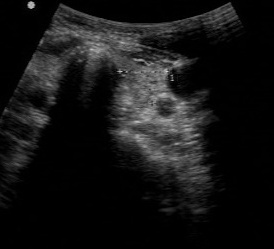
B-mode ultrasound of the thyroid.
The image carries calipers.
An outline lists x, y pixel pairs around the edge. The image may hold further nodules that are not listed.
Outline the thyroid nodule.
[35, 43, 36, 50, 53, 55, 64, 62, 84, 62, 87, 57, 86, 40, 81, 34, 70, 28, 49, 26]
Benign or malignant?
Malignant on needle biopsy.